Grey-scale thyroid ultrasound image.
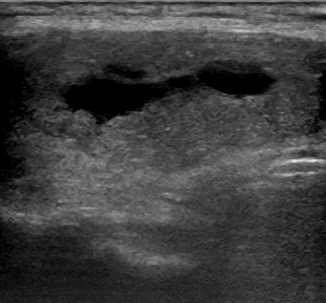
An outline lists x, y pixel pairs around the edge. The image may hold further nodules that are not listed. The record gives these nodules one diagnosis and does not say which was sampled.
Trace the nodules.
A lobed area that may be several touching nodules is marked at [279, 75, 262, 64, 220, 60, 181, 71, 105, 64, 58, 76, 55, 97, 61, 109, 73, 117, 114, 117, 135, 112, 160, 99, 254, 97, 274, 90].
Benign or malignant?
The diagnosis recorded for this image is benign.